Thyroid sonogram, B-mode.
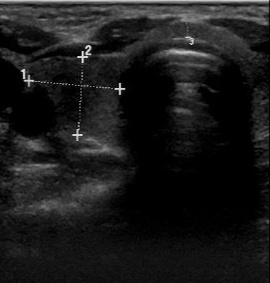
The image carries calipers.
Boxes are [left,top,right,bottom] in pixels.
nodule: [51,66,103,134]
biopsy: benign